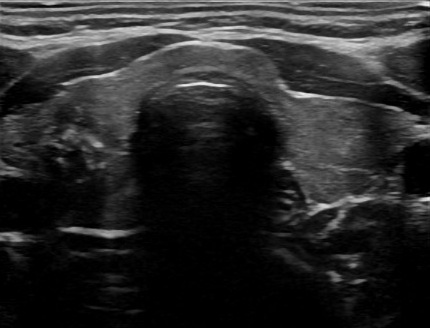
Still image from a thyroid ultrasound examination.
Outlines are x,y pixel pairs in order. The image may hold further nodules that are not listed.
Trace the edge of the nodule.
[134,151,131,141,121,136,112,115,95,118,91,110,98,103,96,96,71,96,54,106,47,122,23,126,13,141,15,149,2,155,1,162,35,171,72,186,89,184]
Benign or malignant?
Needle biopsy: malignant.